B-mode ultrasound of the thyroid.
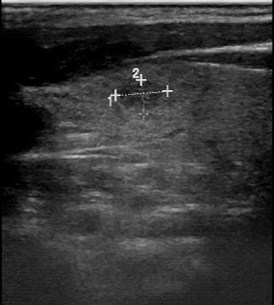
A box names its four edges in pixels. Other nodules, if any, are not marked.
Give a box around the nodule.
left=108, top=75, right=169, bottom=121
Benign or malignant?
Needle biopsy: benign.